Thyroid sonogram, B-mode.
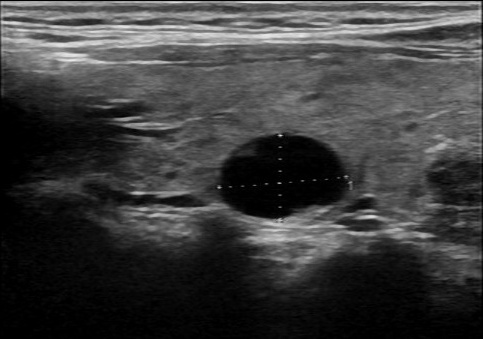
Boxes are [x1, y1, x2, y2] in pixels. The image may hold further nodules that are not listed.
{"nodules": [{"box": [215, 131, 354, 219]}], "biopsy": "benign"}